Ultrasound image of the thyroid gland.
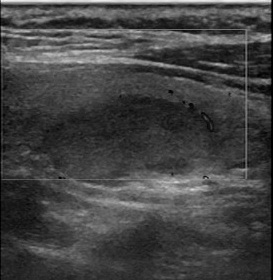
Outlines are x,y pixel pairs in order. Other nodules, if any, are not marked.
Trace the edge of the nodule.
[6,132,14,153,36,180,89,197,248,170,271,162,273,154,272,124,240,100,218,95,125,92,75,105,30,106,16,112]
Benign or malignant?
Needle biopsy: benign.